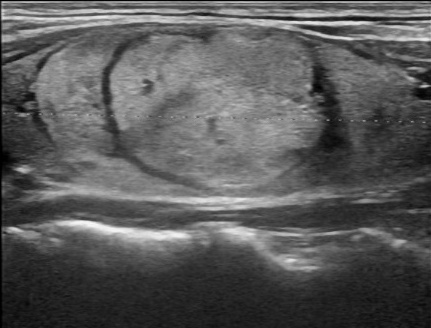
B-mode thyroid ultrasound.
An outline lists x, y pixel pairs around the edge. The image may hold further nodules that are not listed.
{"nodules": [{"outline": [348, 150, 340, 70, 315, 40, 262, 28, 87, 39, 45, 59, 33, 88, 42, 135, 65, 163, 114, 188, 183, 201, 321, 190]}], "biopsy": "benign"}